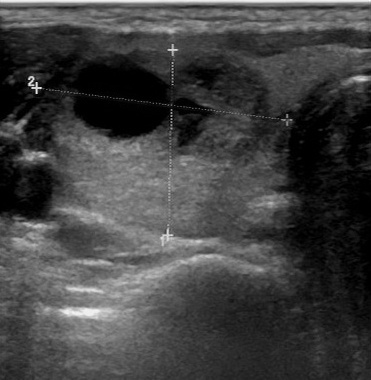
Grey-scale thyroid ultrasound image.
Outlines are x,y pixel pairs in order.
Ultrasound: A focal thyroid nodule is seen at [69,72,65,85,74,114,115,141,152,131,174,155,236,167,254,166,263,149,273,171,290,178,294,109,278,120,273,116,264,75,249,62,215,56,164,74,108,50,85,55].
Biopsy: benign.